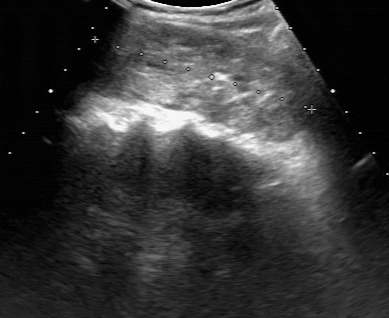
B-mode thyroid ultrasound.
The image carries calipers.
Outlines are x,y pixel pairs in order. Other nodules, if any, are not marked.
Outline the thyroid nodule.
[92,32,92,83,103,98,193,115,232,135,266,145,293,142,323,114,323,95,307,71,282,54,236,34,160,17,116,18]
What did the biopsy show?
Biopsy result: benign.